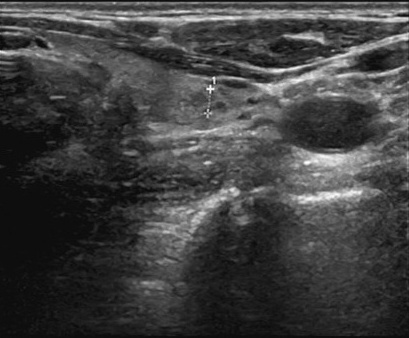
Still image from a thyroid ultrasound examination.
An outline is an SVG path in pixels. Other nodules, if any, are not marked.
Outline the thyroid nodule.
M188 101V112L191 117L207 121L227 122L250 121L275 113L281 105L275 93L267 86L239 76H230L225 79L204 78L191 92Z
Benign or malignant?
Benign.